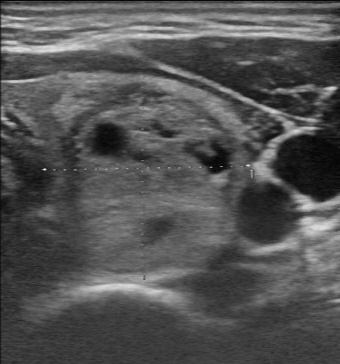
Thyroid sonogram, B-mode.
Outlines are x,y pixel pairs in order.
Nodule: [161,80,120,81,99,89,76,105,57,129,60,172,55,216,75,259,107,274,183,267,219,255,240,197,232,128,194,94]
Biopsy result: benign